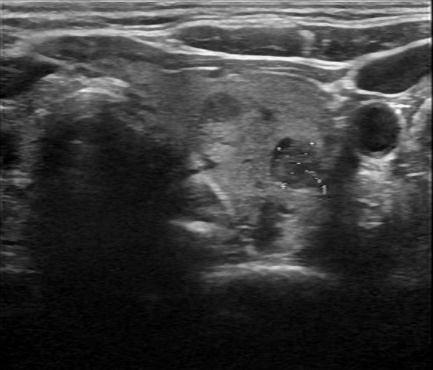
Still image from a thyroid ultrasound examination.
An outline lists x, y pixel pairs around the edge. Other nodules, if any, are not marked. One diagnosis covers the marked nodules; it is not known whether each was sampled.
{"nodules": [{"outline": [195, 106, 193, 126, 200, 141, 231, 150, 265, 144, 279, 116, 266, 101, 251, 90, 231, 84, 206, 95, 205, 92]}, {"outline": [328, 144, 315, 133, 288, 135, 275, 141, 268, 151, 269, 181, 274, 191, 288, 194, 312, 193, 322, 189, 333, 175, 334, 154]}], "recorded_diagnosis": "benign"}